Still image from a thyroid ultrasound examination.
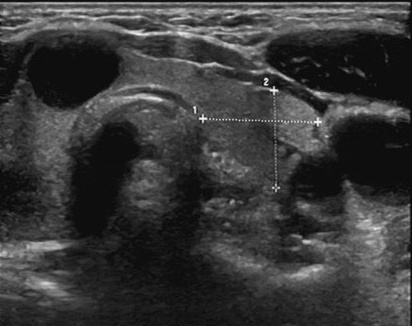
Calipers are visible.
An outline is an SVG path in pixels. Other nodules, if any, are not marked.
A nodule is marked at M104 35L55 34L36 46L27 58L26 70L31 90L40 103L54 112L73 111L106 91L121 77L127 64L119 48Z. It was benign on biopsy.